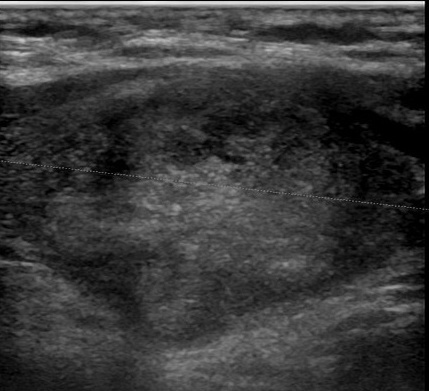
B-mode ultrasound of the thyroid.
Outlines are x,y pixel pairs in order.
Finding: A nodule is marked at [0,123,0,261,40,262,158,356,219,349,302,316,429,237,421,153,263,86,145,74].
Biopsy outcome: malignant.